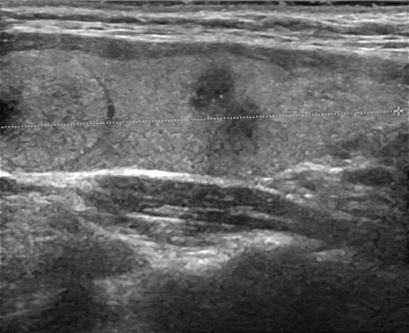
Still image from a thyroid ultrasound examination.
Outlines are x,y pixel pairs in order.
A focal thyroid nodule is seen at [235,78,228,69,207,70,201,75,193,86,190,105,200,108,216,109,228,104,234,99,237,91]. It was malignant on biopsy.